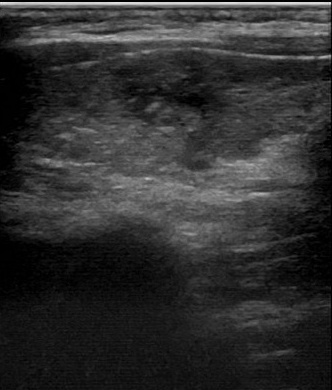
B-mode ultrasound of the thyroid.
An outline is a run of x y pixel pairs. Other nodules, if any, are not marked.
Ultrasound: The nodule is at 207 55 201 49 154 54 123 62 111 71 109 102 124 122 146 133 163 138 184 138 200 130 211 115 213 100 206 75. Its width is about a third of the image's.
Biopsy: malignant.